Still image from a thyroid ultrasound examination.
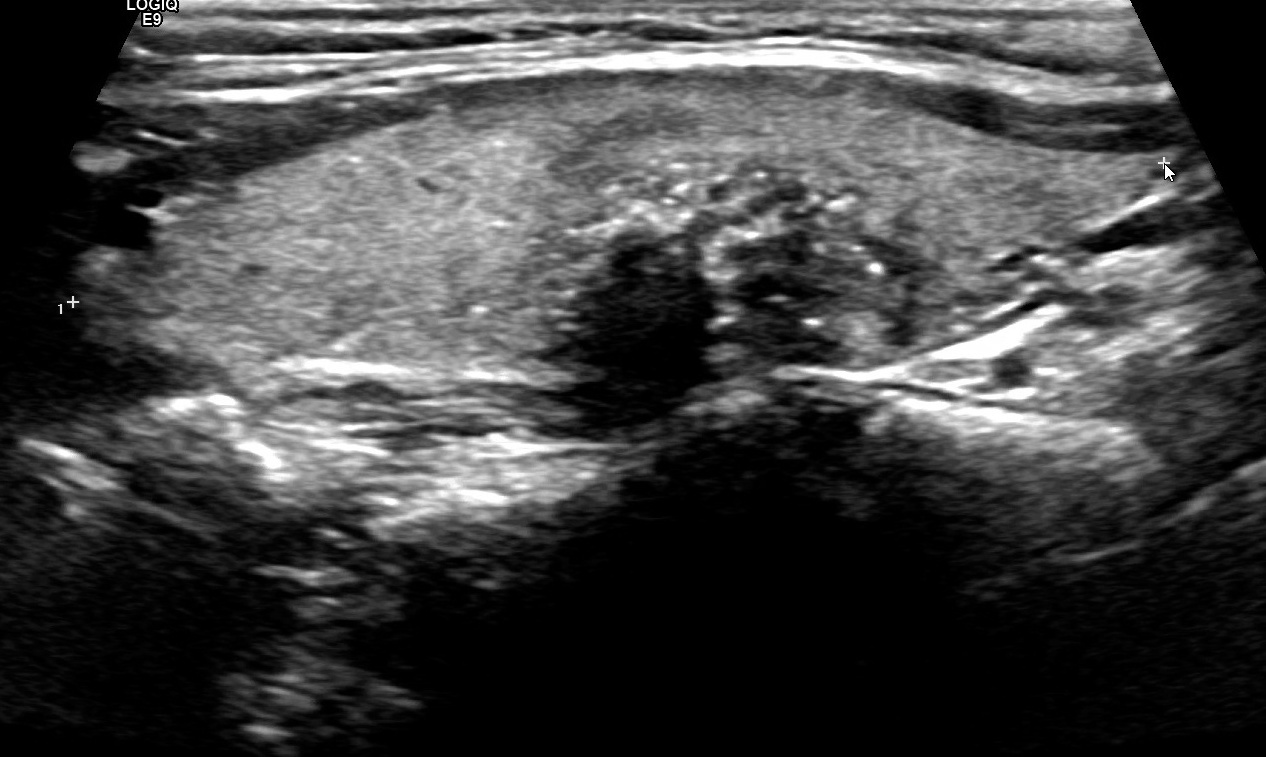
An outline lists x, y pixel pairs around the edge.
Nodule: [913, 202, 863, 168, 760, 142, 639, 160, 576, 195, 544, 225, 514, 299, 521, 395, 535, 432, 601, 448, 653, 435, 786, 365, 866, 375, 933, 340, 940, 292, 933, 241]
Biopsy result: malignant